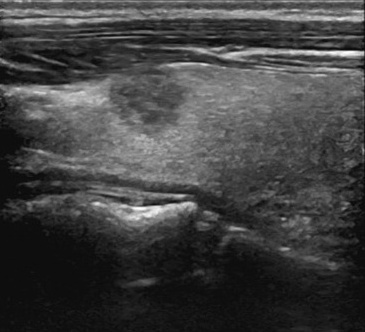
Thyroid sonogram, B-mode.
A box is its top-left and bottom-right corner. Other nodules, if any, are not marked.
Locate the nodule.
(109, 66), (188, 135)
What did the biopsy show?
Benign.